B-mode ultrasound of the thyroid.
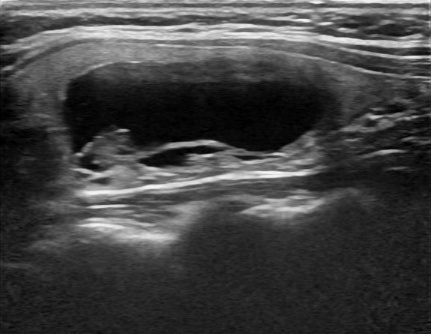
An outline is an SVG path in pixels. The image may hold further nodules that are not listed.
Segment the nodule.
M341 85L310 62L284 57L98 62L84 66L62 87L58 131L66 154L94 170L139 150L195 141L274 153L319 132L338 115Z
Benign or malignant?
Benign.